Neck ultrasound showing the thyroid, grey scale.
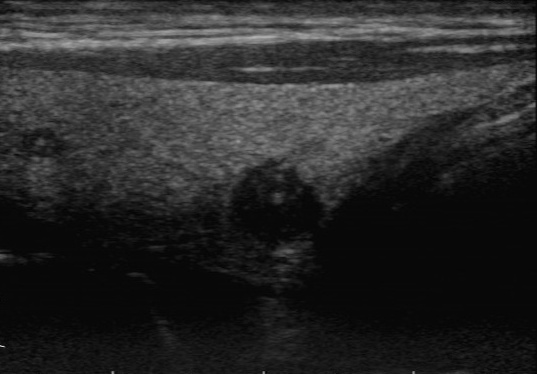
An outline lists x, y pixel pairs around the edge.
nodule: [242, 165, 236, 178, 235, 189, 237, 195, 248, 202, 268, 204, 297, 201, 308, 192, 313, 184, 313, 177, 306, 168, 288, 159, 270, 156]
biopsy: malignant